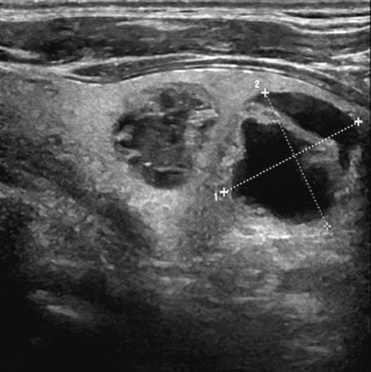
B-mode ultrasound of the thyroid.
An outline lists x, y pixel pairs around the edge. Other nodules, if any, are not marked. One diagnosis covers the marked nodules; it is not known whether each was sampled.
{"nodules": [{"outline": [193, 80, 163, 79, 126, 94, 118, 117, 108, 129, 106, 142, 110, 156, 129, 178, 144, 185, 174, 189, 186, 185, 202, 171, 220, 119, 220, 106, 211, 90]}, {"outline": [249, 97, 239, 106, 223, 140, 219, 162, 222, 193, 234, 203, 289, 224, 306, 225, 334, 214, 348, 189, 355, 162, 357, 130, 350, 117, 340, 108, 308, 93, 270, 91]}], "recorded_diagnosis": "benign"}